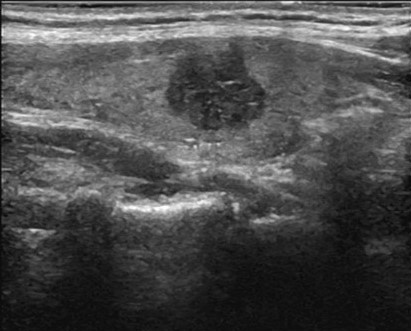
B-mode ultrasound of the thyroid.
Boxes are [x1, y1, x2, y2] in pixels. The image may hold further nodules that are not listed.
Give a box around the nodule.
[163, 39, 267, 132]
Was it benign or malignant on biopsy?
Malignant.